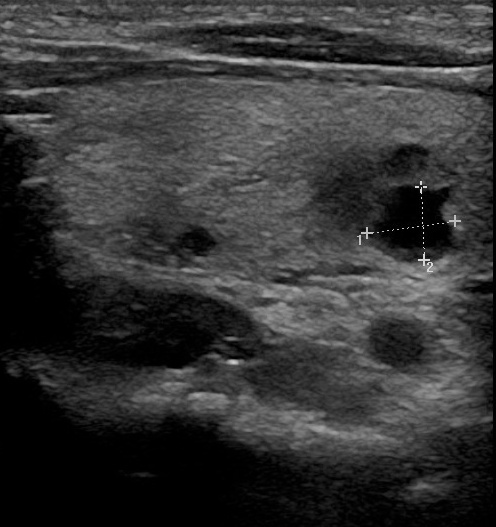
Still image from a thyroid ultrasound examination.
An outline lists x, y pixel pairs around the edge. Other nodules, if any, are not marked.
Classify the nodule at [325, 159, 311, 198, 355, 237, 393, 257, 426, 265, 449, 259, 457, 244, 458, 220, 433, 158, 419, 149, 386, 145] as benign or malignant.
Benign.